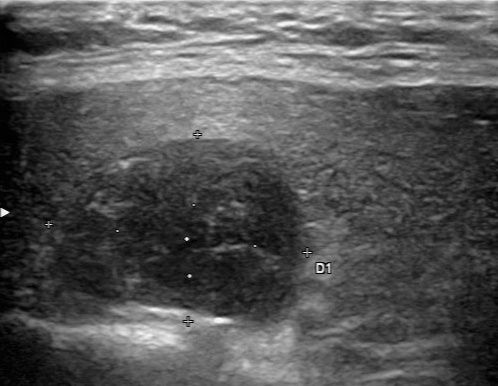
Thyroid sonogram, B-mode.
Calipers have been placed.
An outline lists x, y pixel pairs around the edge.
Benign nodule (needle biopsy): [296, 180, 279, 157, 261, 148, 200, 136, 59, 167, 25, 200, 24, 265, 63, 289, 128, 305, 234, 321, 278, 320, 299, 305, 300, 264, 307, 251].